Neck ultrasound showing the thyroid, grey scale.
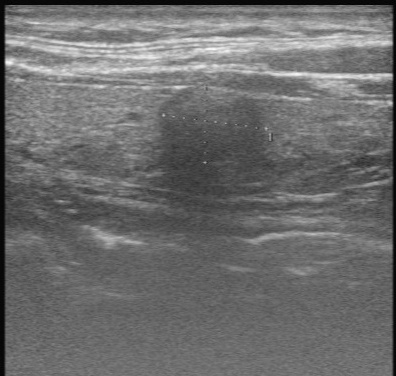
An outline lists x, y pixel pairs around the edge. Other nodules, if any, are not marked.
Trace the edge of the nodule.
[158, 116, 159, 149, 167, 158, 186, 167, 238, 164, 251, 157, 265, 130, 256, 101, 227, 86, 203, 86, 178, 92, 166, 103]
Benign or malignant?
Benign.